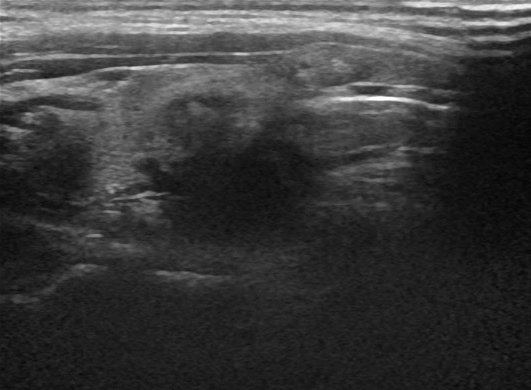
B-mode thyroid ultrasound.
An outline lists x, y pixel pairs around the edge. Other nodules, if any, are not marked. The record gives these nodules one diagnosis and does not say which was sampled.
{"nodules": [{"outline": [158, 112, 160, 129, 167, 145, 180, 151, 222, 151, 231, 147, 238, 139, 241, 130, 242, 113, 247, 103, 244, 94, 187, 94, 174, 99]}, {"outline": [286, 79, 313, 89, 368, 76, 373, 69, 368, 59, 339, 54, 318, 54, 303, 57, 288, 66]}], "recorded_diagnosis": "benign"}